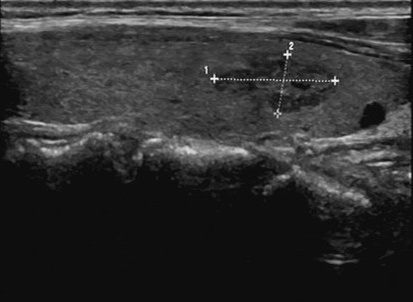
B-mode thyroid ultrasound.
The image carries calipers.
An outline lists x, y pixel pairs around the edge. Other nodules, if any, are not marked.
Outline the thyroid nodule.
[214, 70, 214, 82, 221, 93, 271, 111, 289, 113, 312, 110, 330, 101, 337, 91, 339, 82, 335, 72, 319, 59, 308, 53, 290, 51, 244, 53, 227, 59]
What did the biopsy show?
Benign.